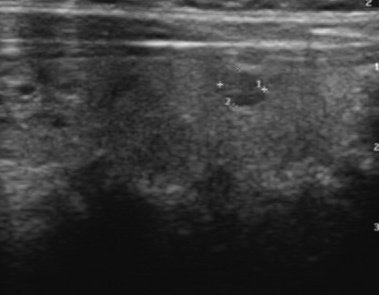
Still image from a thyroid ultrasound examination.
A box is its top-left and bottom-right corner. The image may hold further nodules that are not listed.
Benign nodule (needle biopsy): (219, 71), (266, 107).